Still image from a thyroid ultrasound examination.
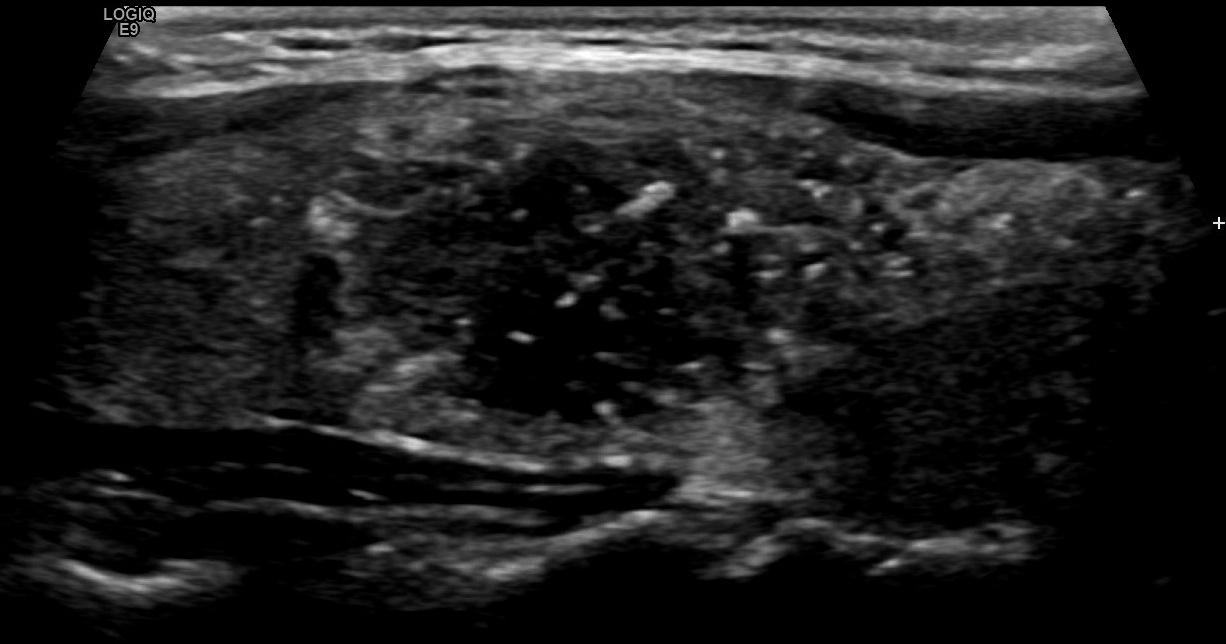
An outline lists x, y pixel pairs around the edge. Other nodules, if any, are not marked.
{"nodules": [{"outline": [288, 338, 300, 385, 370, 432, 654, 464, 787, 348, 794, 315, 1135, 262, 1184, 237, 1192, 201, 1175, 175, 946, 172, 746, 112, 372, 112, 307, 194]}], "biopsy": "malignant"}